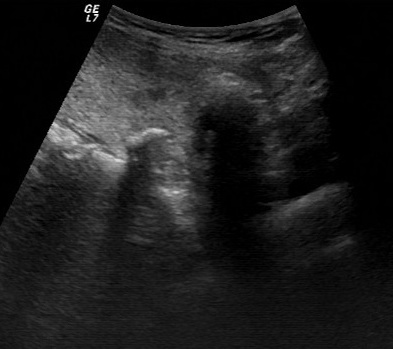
Thyroid sonogram, B-mode.
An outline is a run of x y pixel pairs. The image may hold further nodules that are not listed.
Finding: Thyroid nodule: 133 134 130 140 132 149 148 165 152 171 161 178 173 182 183 182 192 177 191 161 185 149 179 145 175 139 166 131 156 127 145 128.
Biopsy outcome: benign.